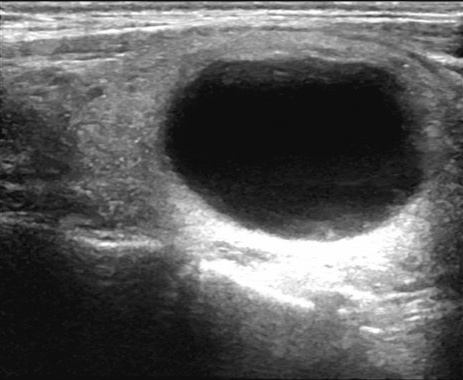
B-mode thyroid ultrasound.
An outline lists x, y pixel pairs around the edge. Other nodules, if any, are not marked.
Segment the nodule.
[160, 117, 156, 141, 176, 179, 211, 213, 263, 236, 317, 241, 375, 231, 412, 202, 428, 164, 427, 112, 413, 84, 384, 66, 354, 60, 214, 60, 176, 88]
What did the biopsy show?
Cytology from needle biopsy was benign.